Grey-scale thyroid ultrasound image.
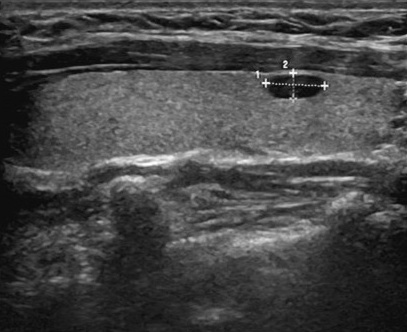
The image carries calipers.
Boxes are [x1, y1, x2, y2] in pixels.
There is a thyroid nodule at [261, 72, 327, 99]. It spans about a sixth of the image width. It was benign on biopsy.